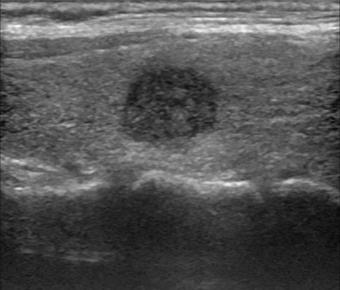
Grey-scale thyroid ultrasound image.
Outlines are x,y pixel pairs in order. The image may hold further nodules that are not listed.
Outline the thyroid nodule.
[116,131,129,140,147,142,159,150,166,148,176,139,197,138,220,129,220,89,213,77,191,65,158,66,149,63,138,67,125,92]
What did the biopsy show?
Malignant.